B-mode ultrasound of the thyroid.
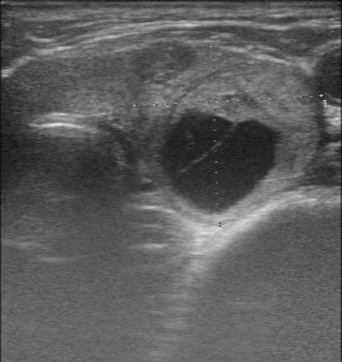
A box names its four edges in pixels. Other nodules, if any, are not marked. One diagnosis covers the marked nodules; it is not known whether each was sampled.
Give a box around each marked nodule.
There are two marked nodules (left to right): left=128, top=39, right=196, bottom=79; left=160, top=68, right=322, bottom=223.
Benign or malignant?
The diagnosis recorded for this image is benign.